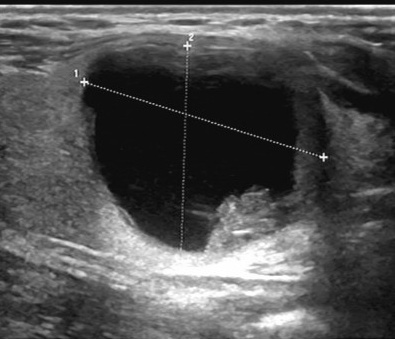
Thyroid sonogram, B-mode.
The image carries calipers.
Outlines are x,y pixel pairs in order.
Finding: The nodule is at [89,60,79,121,90,162,144,234,170,247,238,248,311,218,324,202,331,177,328,128,319,93,291,53,187,35,132,35]. Its width is about three fifths of the image's.
Biopsy outcome: benign.